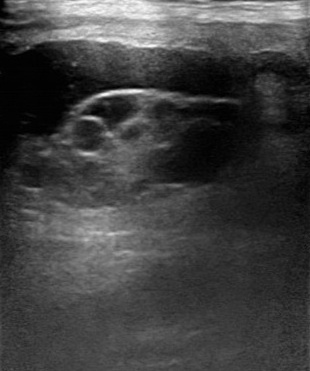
Thyroid sonogram, B-mode.
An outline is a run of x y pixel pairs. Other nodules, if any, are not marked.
There is a thyroid nodule at 1 64 0 171 29 196 97 216 222 182 310 180 310 64 290 54 67 36 10 52.